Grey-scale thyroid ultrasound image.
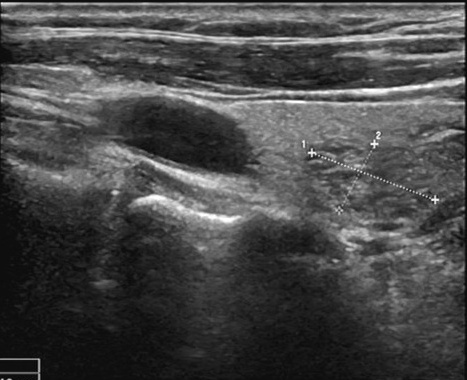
The image carries calipers.
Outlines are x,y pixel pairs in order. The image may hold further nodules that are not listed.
Nodule: [309,151,306,168,315,196,323,208,338,219,371,226,401,225,424,216,438,205,438,184,429,164,416,152,391,141,362,134,335,134,318,140]
Biopsy result: benign